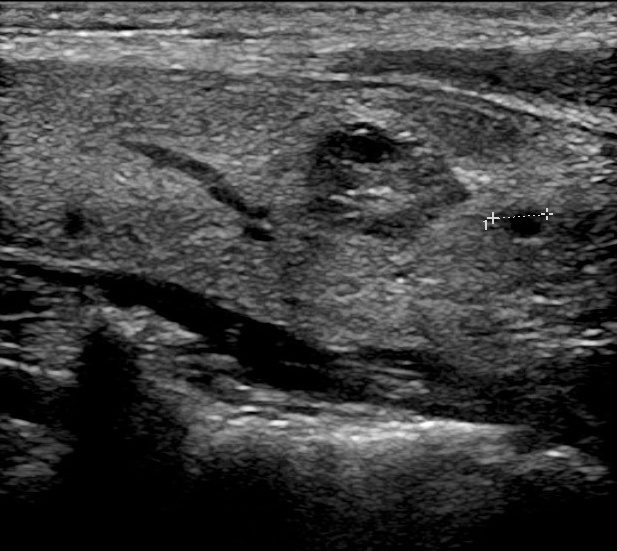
Still image from a thyroid ultrasound examination.
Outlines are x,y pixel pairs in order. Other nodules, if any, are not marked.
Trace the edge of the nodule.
[310,144,302,179,304,203,311,218,326,227,374,240,405,241,441,221,460,201,464,186,456,166,433,141,410,125,334,122]
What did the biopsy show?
Benign on needle biopsy.